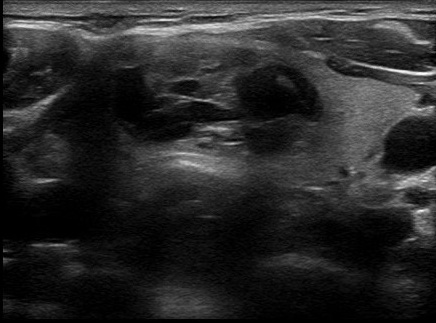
Grey-scale thyroid ultrasound image.
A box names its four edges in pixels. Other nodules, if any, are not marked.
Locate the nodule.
left=109, top=41, right=325, bottom=160
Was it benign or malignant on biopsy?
Biopsy result: benign.